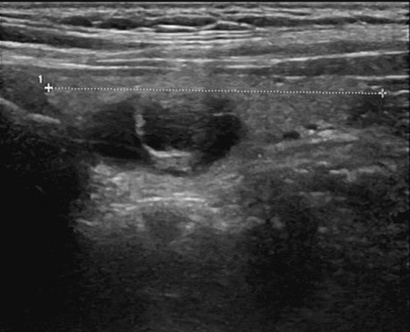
Grey-scale thyroid ultrasound image.
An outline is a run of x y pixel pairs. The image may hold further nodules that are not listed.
A focal thyroid nodule is seen at 246 100 221 81 181 80 142 86 96 104 89 117 93 142 104 154 167 171 210 167 231 154 242 141. Benign on needle biopsy.